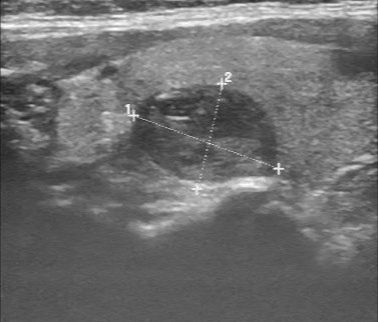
B-mode thyroid ultrasound.
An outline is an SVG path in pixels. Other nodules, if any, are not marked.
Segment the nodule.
M131 106L129 131L138 158L178 188L198 192L263 190L288 171V146L280 125L262 100L239 86L209 78H167L139 94Z
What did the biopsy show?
Benign.